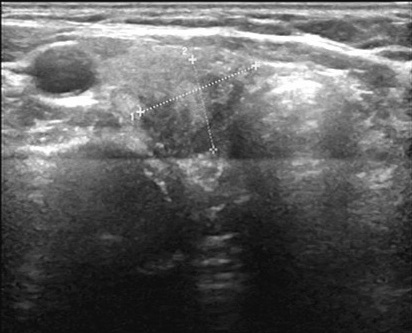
Still image from a thyroid ultrasound examination.
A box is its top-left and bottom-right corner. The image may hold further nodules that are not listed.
Ultrasound: A focal thyroid nodule is seen at (143, 54), (252, 153). It spans about a quarter of the image width.
Biopsy: malignant.